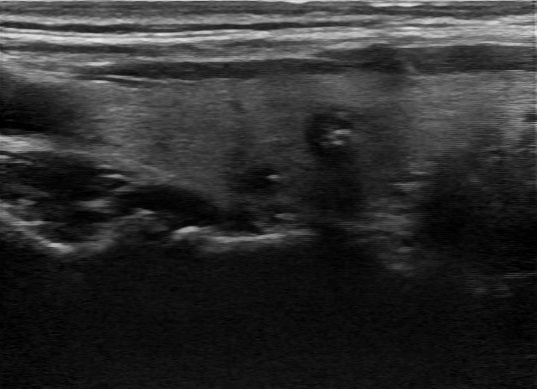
Still image from a thyroid ultrasound examination.
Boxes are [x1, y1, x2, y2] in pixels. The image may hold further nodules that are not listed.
{"nodules": [{"box": [301, 111, 384, 176]}], "biopsy": "malignant"}